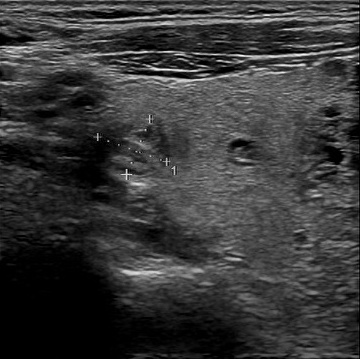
Still image from a thyroid ultrasound examination.
Calipers are visible.
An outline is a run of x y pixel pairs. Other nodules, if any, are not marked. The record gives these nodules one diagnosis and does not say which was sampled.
Findings: There are two marked nodules (left to right): 97 134 94 146 100 160 120 180 127 183 159 179 167 174 174 165 176 151 173 134 158 118 120 118; 236 138 232 140 229 145 229 154 235 162 247 164 251 162 255 157 255 144 250 139.
Recorded diagnosis: benign, recorded for the image as a whole.